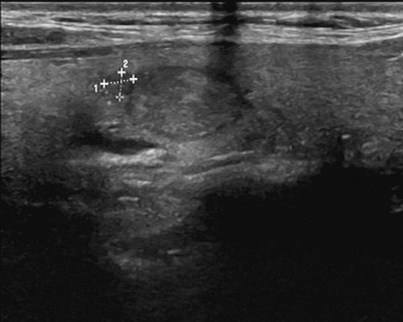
B-mode thyroid ultrasound.
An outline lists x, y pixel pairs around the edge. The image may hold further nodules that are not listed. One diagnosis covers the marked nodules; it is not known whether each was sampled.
Nodule: [102, 79, 105, 95, 110, 99, 122, 96, 137, 125, 173, 140, 194, 140, 224, 129, 235, 120, 245, 101, 232, 80, 196, 65, 149, 70, 135, 82, 128, 69, 116, 68] (lobed; may hold touching nodules)
Recorded diagnosis: benign (for the image as a whole)